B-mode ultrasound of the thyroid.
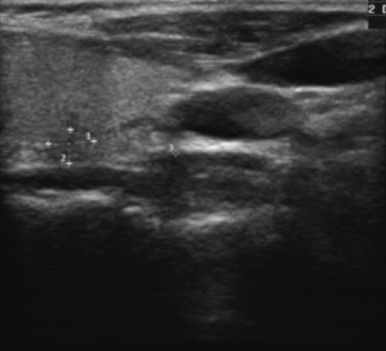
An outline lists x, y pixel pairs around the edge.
A nodule is marked at [47, 130, 42, 140, 42, 151, 48, 163, 57, 168, 76, 168, 90, 163, 94, 158, 100, 143, 100, 136, 98, 132, 87, 125, 77, 122, 59, 123].